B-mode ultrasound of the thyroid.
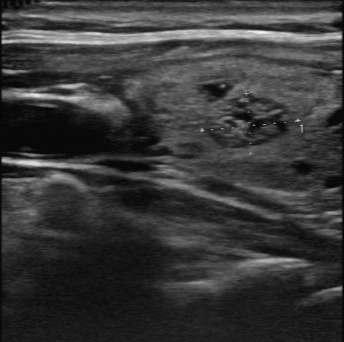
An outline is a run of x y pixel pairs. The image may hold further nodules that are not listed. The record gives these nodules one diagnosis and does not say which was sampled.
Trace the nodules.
Two nodules are marked, from left to right: 230 77 208 70 169 80 147 89 155 114 193 110 200 108 224 92; 208 113 206 135 222 152 263 148 290 133 286 109 267 100 235 100.
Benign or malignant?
The diagnosis recorded for this image is benign.